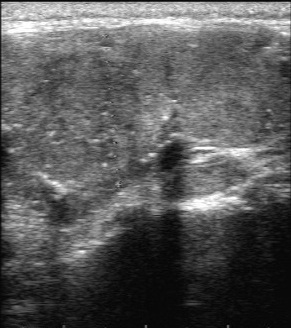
B-mode thyroid ultrasound.
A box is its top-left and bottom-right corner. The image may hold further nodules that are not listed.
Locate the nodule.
(2, 30), (190, 232)
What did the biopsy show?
Needle biopsy: malignant.